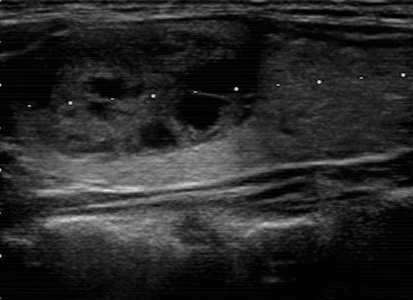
B-mode ultrasound of the thyroid.
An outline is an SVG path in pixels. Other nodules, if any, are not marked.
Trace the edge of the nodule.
M259 26L241 16H151L14 28L4 35L1 49L6 129L31 147L59 154L179 150L212 139L245 120L254 104L262 63Z
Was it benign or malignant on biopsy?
Cytology from needle biopsy was benign.